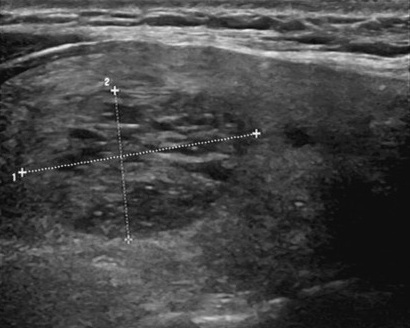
Neck ultrasound showing the thyroid, grey scale.
Calipers are visible.
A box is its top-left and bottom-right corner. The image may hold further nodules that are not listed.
Biopsy-proven benign nodule at (18, 77), (252, 238). It spans about three fifths of the image width.